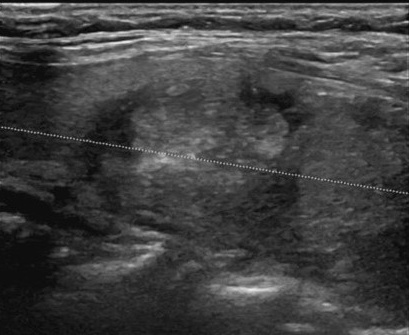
Neck ultrasound showing the thyroid, grey scale.
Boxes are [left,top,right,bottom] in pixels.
Nodule: [85,77,303,225]
Biopsy result: benign